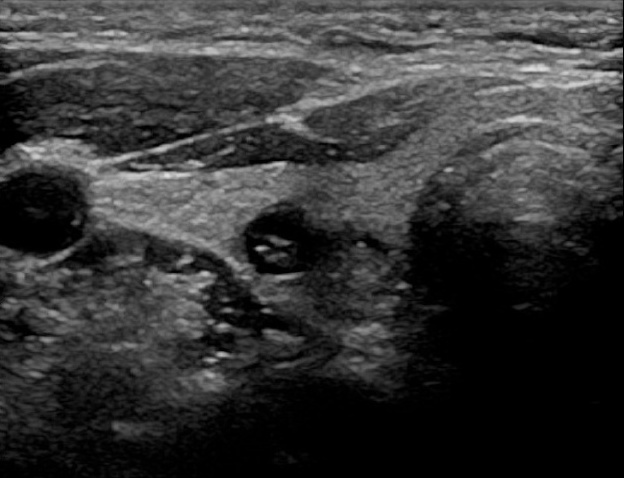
B-mode thyroid ultrasound.
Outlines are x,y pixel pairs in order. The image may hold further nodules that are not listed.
A focal thyroid nodule is seen at [246,221,240,244,243,263,254,272,294,283,309,311,321,320,351,329,381,328,412,310,419,262,415,247,404,235,326,215,289,197,274,197,260,204]. It spans about a quarter of the image width.